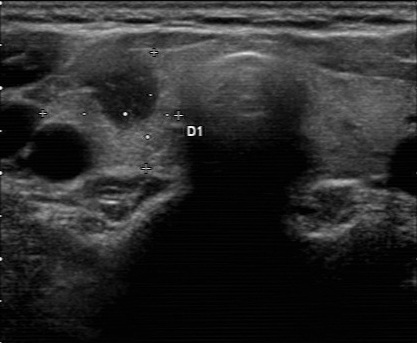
B-mode ultrasound of the thyroid.
Calipers are visible.
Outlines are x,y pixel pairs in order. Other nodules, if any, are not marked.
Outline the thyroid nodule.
[145,62,122,64,88,79,89,90,100,113,108,122,126,131,138,131,151,117,156,106,158,95,157,71]
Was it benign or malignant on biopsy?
Malignant.